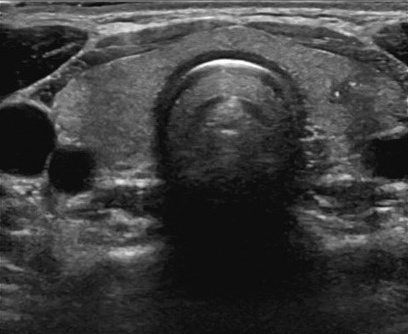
B-mode thyroid ultrasound.
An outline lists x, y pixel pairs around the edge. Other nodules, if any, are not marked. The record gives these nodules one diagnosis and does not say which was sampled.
{"nodules": [{"outline": [378, 65, 360, 57, 350, 57, 348, 66, 351, 71, 349, 73, 330, 73, 328, 79, 330, 83, 327, 89, 326, 98, 338, 106, 345, 106, 353, 98, 351, 91, 355, 86, 374, 87, 379, 83, 377, 79, 380, 72], "may_hold_touching_nodules": true}], "recorded_diagnosis": "malignant"}